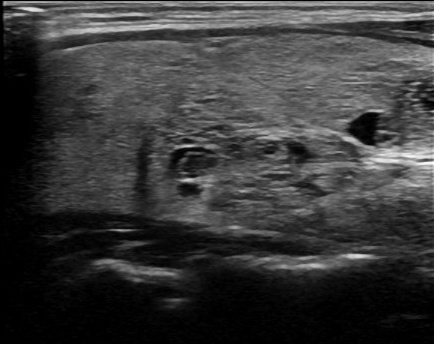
B-mode ultrasound of the thyroid.
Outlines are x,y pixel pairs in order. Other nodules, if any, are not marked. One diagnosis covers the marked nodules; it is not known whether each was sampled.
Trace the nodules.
Two nodules are marked, from left to right: [126,199,133,214,164,222,266,230,278,217,321,200,407,180,413,166,378,160,286,112,268,117,243,95,243,81,203,73,182,84,157,114,145,117,136,135]; [434,79,418,77,402,82,395,94,390,109,359,113,345,121,345,130,363,146,408,157,418,162,434,162].
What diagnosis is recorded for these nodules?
The diagnosis recorded for this image is benign.